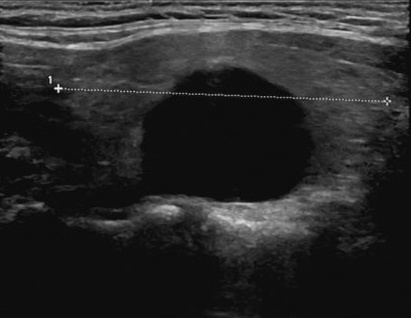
B-mode ultrasound of the thyroid.
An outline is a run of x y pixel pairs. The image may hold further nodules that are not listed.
A thyroid nodule, benign on biopsy, at 143 113 137 146 138 184 148 198 180 194 221 204 278 200 299 193 317 148 308 110 295 93 247 66 230 62 180 73 171 89. Its width is about two fifths of the image's.